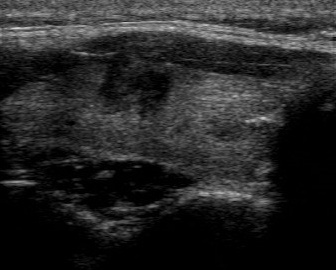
Still image from a thyroid ultrasound examination.
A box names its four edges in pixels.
Malignant nodule (needle biopsy): left=92, top=52, right=174, bottom=114.